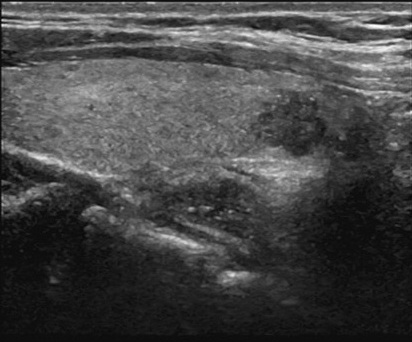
B-mode thyroid ultrasound.
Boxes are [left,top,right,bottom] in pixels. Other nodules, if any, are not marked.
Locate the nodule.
[246,82,332,160]
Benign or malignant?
Cytology from needle biopsy was malignant.